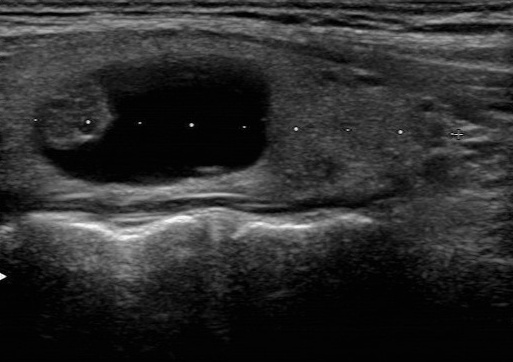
Still image from a thyroid ultrasound examination.
The image carries calipers.
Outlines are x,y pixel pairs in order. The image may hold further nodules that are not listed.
There is a thyroid nodule at [275,76,258,59,211,52,154,53,103,62,52,85,34,101,32,149,46,165,85,185,174,188,226,178,260,165,273,143]. Its width is about half of the image's. Cytology from needle biopsy was benign.